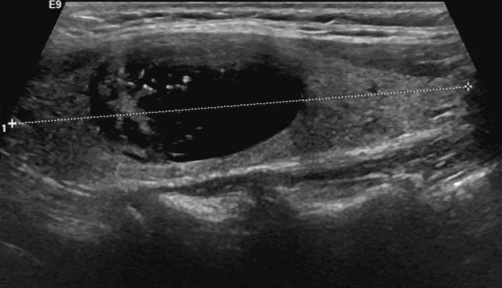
B-mode ultrasound of the thyroid.
Calipers have been placed.
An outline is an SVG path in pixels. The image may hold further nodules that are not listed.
A thyroid nodule, benign on biopsy, at M302 70L292 58L256 47L198 42L146 46L108 57L94 69L86 91L87 117L113 150L139 161L190 163L227 157L258 147L294 120L304 98Z.